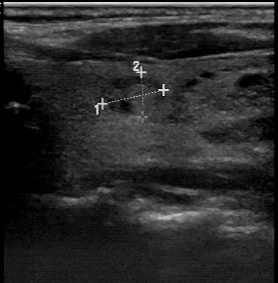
B-mode ultrasound of the thyroid.
Calipers have been placed.
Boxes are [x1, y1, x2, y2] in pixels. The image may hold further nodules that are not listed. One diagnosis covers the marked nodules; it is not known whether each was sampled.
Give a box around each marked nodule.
There are two marked nodules (left to right): [100, 75, 165, 118]; [176, 63, 272, 144].
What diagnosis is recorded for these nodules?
The diagnosis recorded for this image is benign.